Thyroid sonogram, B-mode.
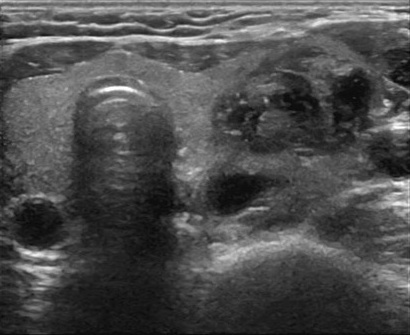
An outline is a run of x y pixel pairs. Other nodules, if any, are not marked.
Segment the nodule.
375 75 325 45 309 43 281 50 219 96 209 114 214 141 266 163 289 157 326 165 375 134 383 110 374 94
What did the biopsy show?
Needle biopsy: malignant.